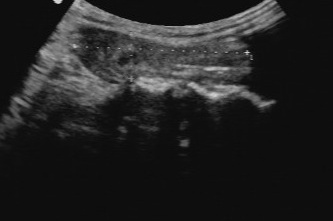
Grey-scale thyroid ultrasound image.
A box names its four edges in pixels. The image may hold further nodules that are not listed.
Thyroid nodule: left=65, top=22, right=257, bottom=100. Needle biopsy: benign.